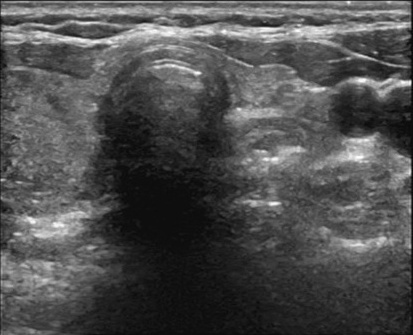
Thyroid sonogram, B-mode.
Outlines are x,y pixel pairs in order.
Findings: A focal thyroid nodule is seen at [16,47,16,61,19,67,85,82,109,75,110,72,105,67,110,60,106,50,111,44,101,40,85,47,53,36,36,36,29,38].
Cytology: malignant.